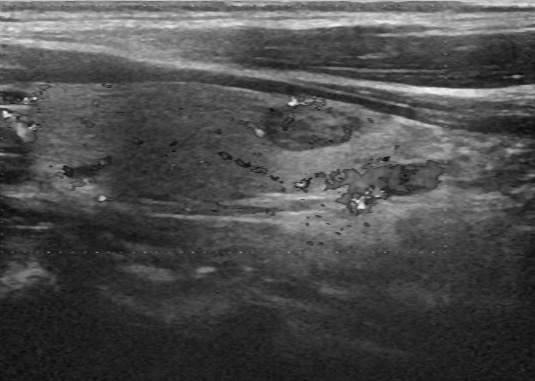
Thyroid ultrasound.
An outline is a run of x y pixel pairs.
Finding: A focal thyroid nodule is seen at 264 114 263 126 269 144 279 151 293 153 316 152 334 142 351 142 358 138 363 124 360 117 325 109 302 101 269 105. Its width is about a fifth of the image's.
Biopsy outcome: benign.